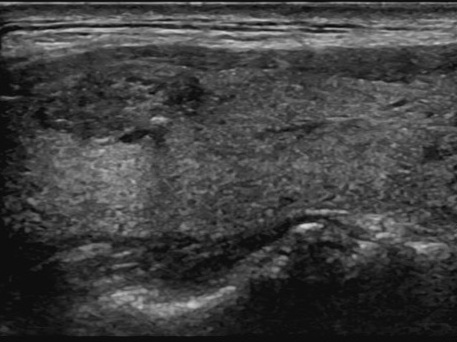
Grey-scale thyroid ultrasound image.
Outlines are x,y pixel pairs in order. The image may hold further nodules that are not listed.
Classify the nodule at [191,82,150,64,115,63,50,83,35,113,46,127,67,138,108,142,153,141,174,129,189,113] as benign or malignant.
Biopsy result: benign.